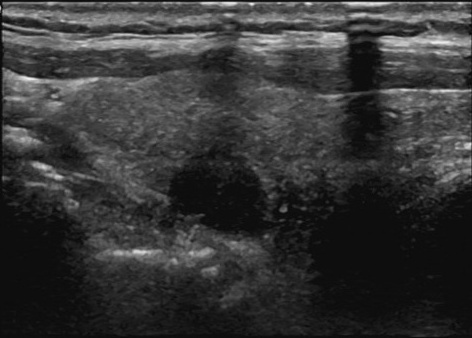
Neck ultrasound showing the thyroid, grey scale.
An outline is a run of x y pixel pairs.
Biopsy-proven benign nodule at 175 175 170 195 179 212 212 232 234 239 255 238 265 232 264 180 259 172 246 162 230 154 200 155 187 162.